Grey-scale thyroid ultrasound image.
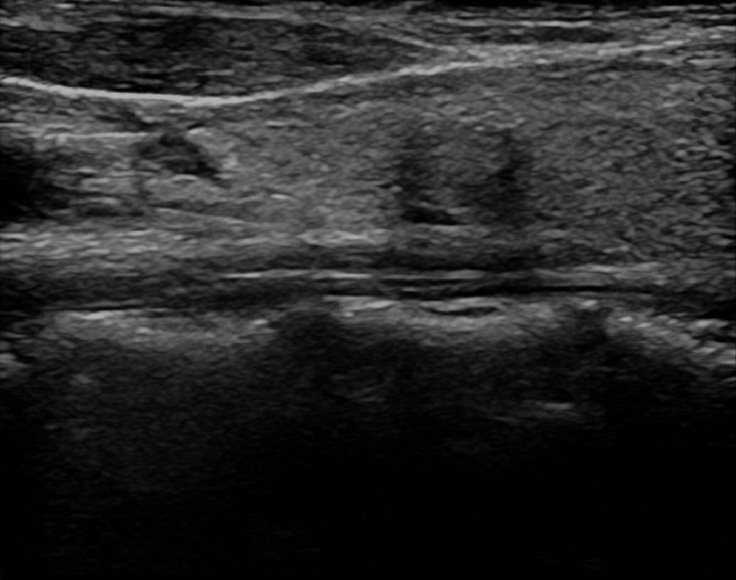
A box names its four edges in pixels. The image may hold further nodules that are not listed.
There is a thyroid nodule at left=377, top=94, right=535, bottom=238. Its width is about a fifth of the image's. Needle biopsy: malignant.